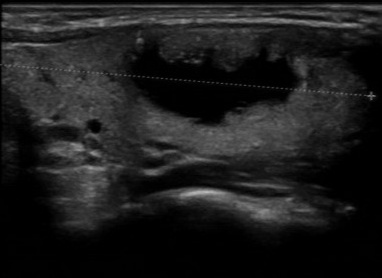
B-mode thyroid ultrasound.
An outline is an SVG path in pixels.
Finding: A focal thyroid nodule is seen at M122 50L127 77L152 107L202 126L227 129L229 116L259 106L292 104L303 84L313 93L324 83L316 67L305 77L288 50L272 59L267 46L254 51L220 44L161 56L156 35L138 34Z. It spans about half of the image width.
Biopsy outcome: benign.